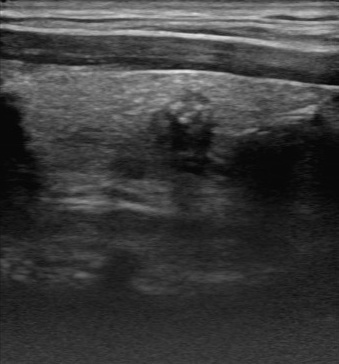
Still image from a thyroid ultrasound examination.
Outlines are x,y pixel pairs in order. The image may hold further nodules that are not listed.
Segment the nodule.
[186,83,176,87,161,99,152,110,150,116,151,136,153,145,169,154,179,157,197,158,204,154,212,145,215,115,205,89,195,84]
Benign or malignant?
Malignant.